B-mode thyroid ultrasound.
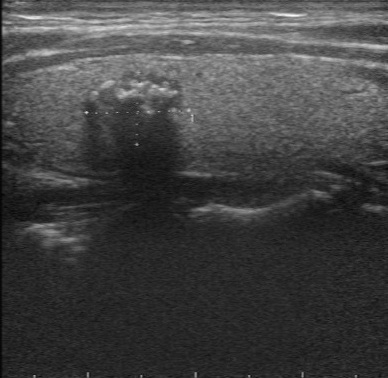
Calipers have been placed.
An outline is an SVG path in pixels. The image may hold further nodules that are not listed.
A thyroid nodule, malignant on biopsy, at M84 89L81 104L84 120L99 131L114 137L136 138L159 135L179 125L185 113L181 84L177 77L124 70L97 77Z. Its width is about a quarter of the image's.